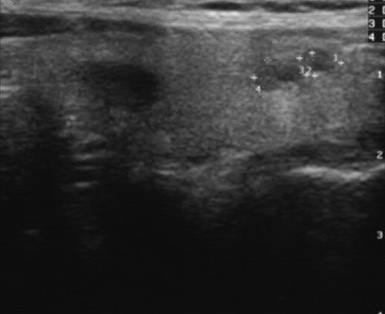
B-mode thyroid ultrasound.
Calipers are visible.
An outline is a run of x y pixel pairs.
Nodule: 338 59 332 51 320 46 302 47 295 53 284 57 264 53 249 62 246 75 250 89 264 94 285 93 304 95 310 93 318 80 332 76 336 72
Biopsy result: malignant